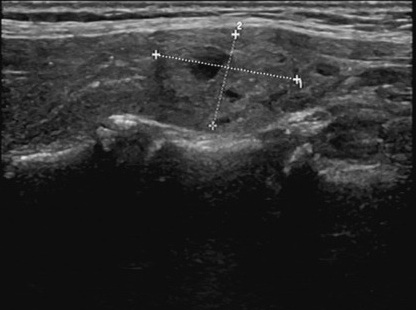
Still image from a thyroid ultrasound examination.
Calipers are visible.
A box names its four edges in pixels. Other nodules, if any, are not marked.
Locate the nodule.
left=160, top=29, right=294, bottom=127
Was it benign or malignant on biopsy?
Benign.